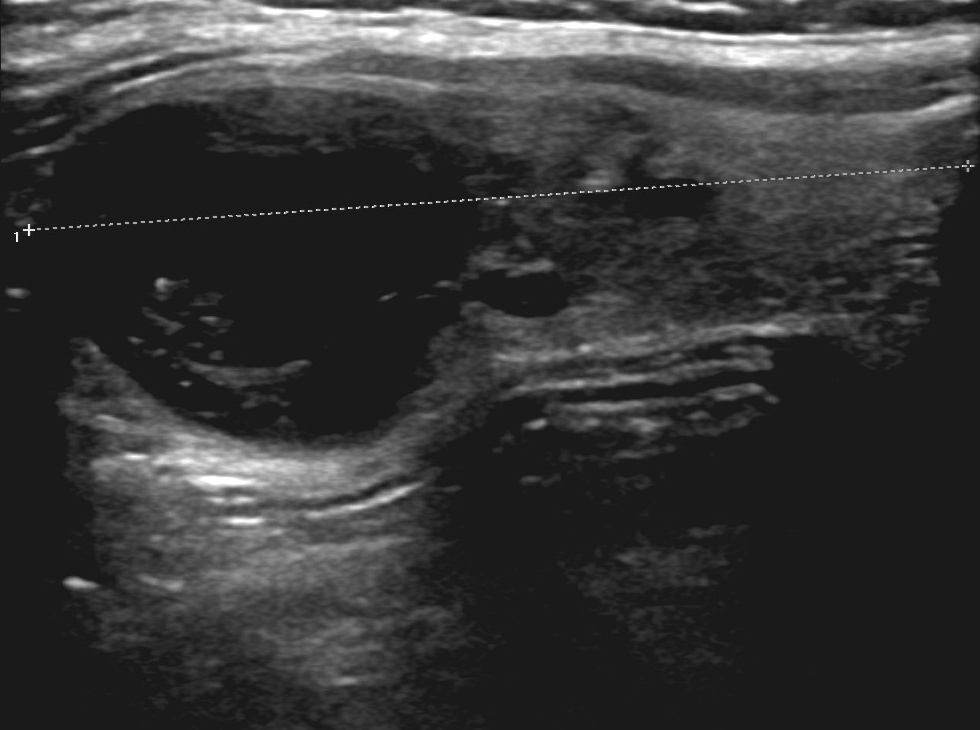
Neck ultrasound showing the thyroid, grey scale.
Calipers have been placed.
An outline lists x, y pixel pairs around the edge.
Biopsy-proven benign nodule at [23, 243, 42, 307, 96, 373, 233, 449, 328, 459, 406, 421, 529, 328, 650, 270, 710, 220, 715, 195, 671, 133, 609, 101, 247, 85, 144, 98, 85, 125, 40, 178]. It spans about two thirds of the image width.